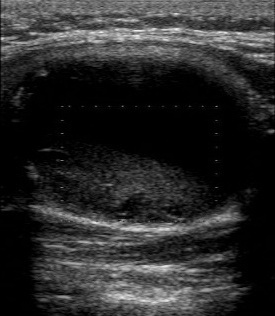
Still image from a thyroid ultrasound examination.
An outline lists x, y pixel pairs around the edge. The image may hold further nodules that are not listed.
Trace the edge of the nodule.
[15, 86, 10, 129, 18, 181, 34, 199, 79, 219, 190, 225, 239, 209, 266, 174, 269, 137, 263, 113, 244, 92, 188, 61, 54, 51, 30, 63]
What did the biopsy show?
Biopsy result: benign.